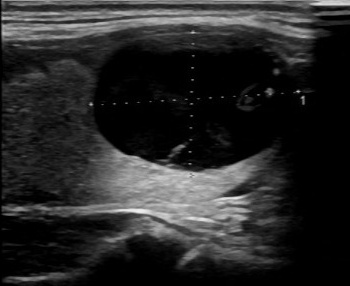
B-mode ultrasound of the thyroid.
Calipers are visible.
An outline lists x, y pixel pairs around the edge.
A thyroid nodule, benign on biopsy, at [286, 41, 246, 26, 132, 28, 104, 37, 89, 58, 88, 123, 107, 146, 162, 166, 208, 171, 248, 162, 284, 142, 298, 119, 298, 80]. It spans about three fifths of the image width.